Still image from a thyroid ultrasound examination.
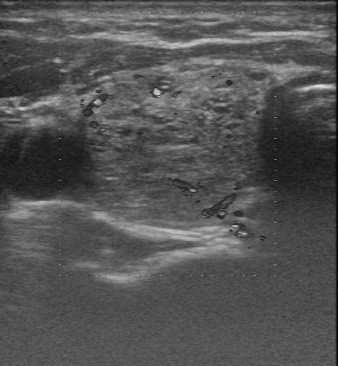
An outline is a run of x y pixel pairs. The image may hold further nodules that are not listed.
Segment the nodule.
107 81 94 92 86 123 94 193 106 216 129 226 201 227 221 216 246 187 250 168 250 115 238 87 222 81 179 84 135 77
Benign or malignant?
Benign.